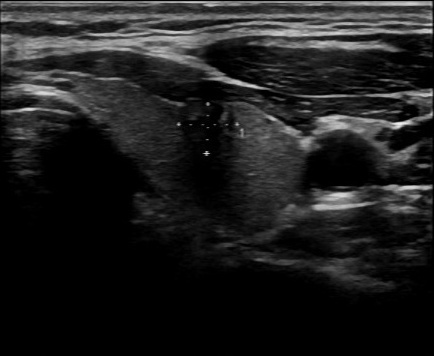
Grey-scale thyroid ultrasound image.
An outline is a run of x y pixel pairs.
A focal thyroid nodule is seen at 178 106 177 121 180 128 189 138 202 146 210 148 222 147 228 145 239 137 241 125 238 113 233 105 212 96 200 95 193 96 183 101. Cytology from needle biopsy was malignant.